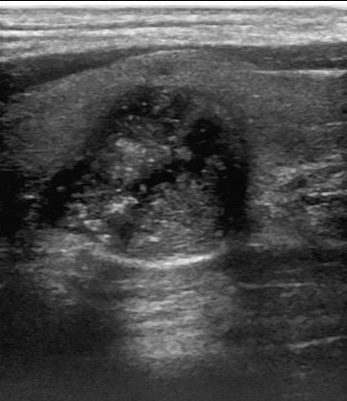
Grey-scale thyroid ultrasound image.
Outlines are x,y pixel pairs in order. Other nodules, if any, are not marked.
Thyroid nodule: [246,131,225,99,200,87,130,86,100,117,74,157,41,182,34,225,126,258,176,258,216,250,238,239,244,227,250,189]. Cytology from needle biopsy was malignant.